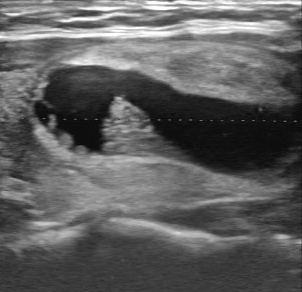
Thyroid sonogram, B-mode.
Calipers are visible.
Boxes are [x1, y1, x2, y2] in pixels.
Finding: Thyroid nodule: [31, 43, 298, 189].
Biopsy outcome: benign.